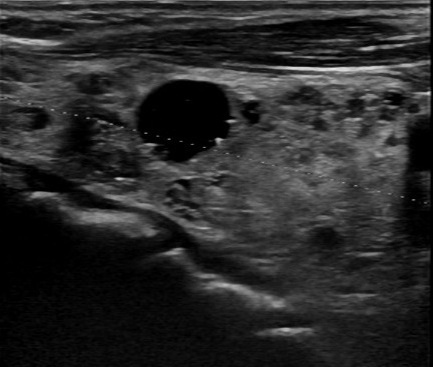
B-mode thyroid ultrasound.
Calipers are visible.
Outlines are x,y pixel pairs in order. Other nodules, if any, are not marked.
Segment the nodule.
[0,64,2,142,309,269,404,285,419,94,371,82,279,87]
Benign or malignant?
Benign.